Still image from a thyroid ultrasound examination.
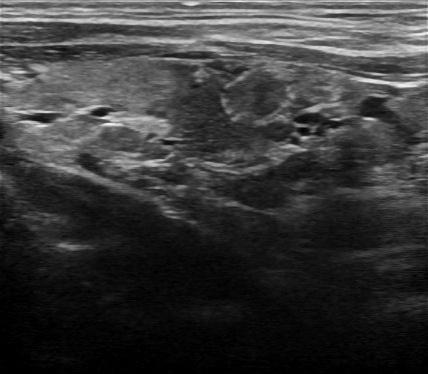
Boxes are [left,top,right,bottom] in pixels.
A focal thyroid nodule is seen at [218,66,294,122]. Its width is about a sixth of the image's. It was malignant on biopsy.